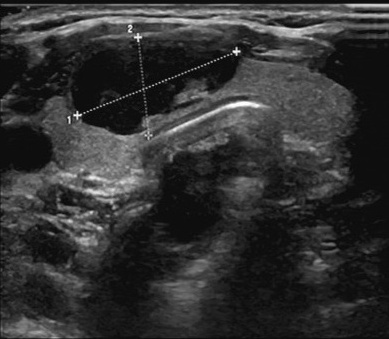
Thyroid sonogram, B-mode.
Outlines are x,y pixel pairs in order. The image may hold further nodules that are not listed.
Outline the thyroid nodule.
[240,52,224,34,116,35,91,39,70,64,66,101,86,123,116,134,143,132,172,112,207,99,230,81,237,72]
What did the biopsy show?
Benign.